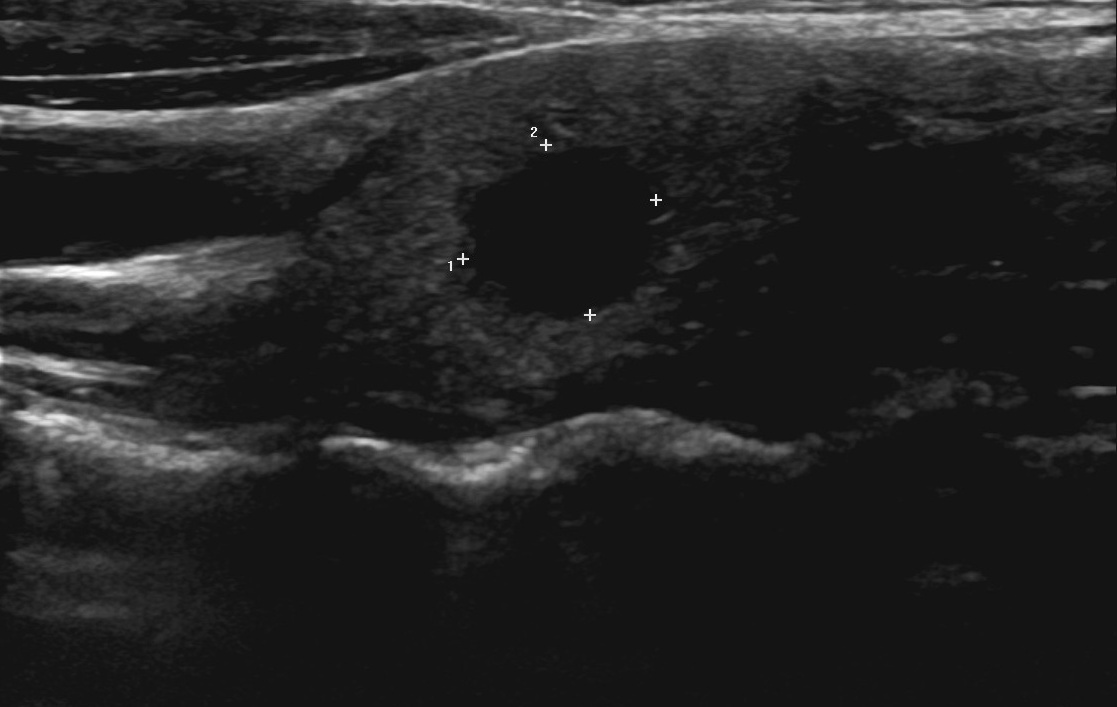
Neck ultrasound showing the thyroid, grey scale.
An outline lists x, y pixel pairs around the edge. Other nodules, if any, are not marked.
Malignant nodule (needle biopsy): [604, 145, 552, 143, 510, 157, 458, 203, 466, 268, 487, 297, 516, 312, 556, 322, 602, 310, 626, 297, 652, 273, 663, 240, 663, 204, 650, 175, 633, 158].